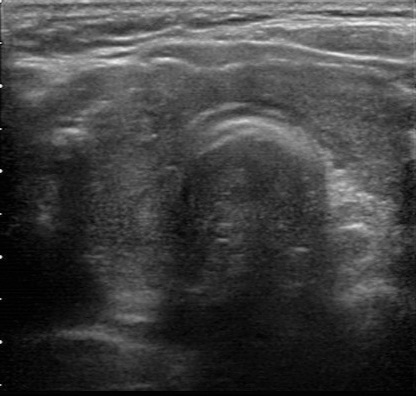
Thyroid sonogram, B-mode.
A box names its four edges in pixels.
The nodule is at left=126, top=106, right=164, bottom=146. It spans about a tenth of the image width. It is recorded as benign.